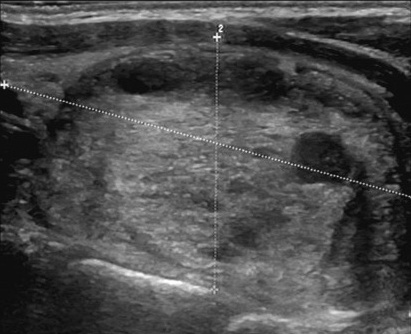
Grey-scale thyroid ultrasound image.
Calipers have been placed.
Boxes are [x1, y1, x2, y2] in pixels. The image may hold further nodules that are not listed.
The nodule is at [29, 52, 409, 309]. Cytology from needle biopsy was benign.